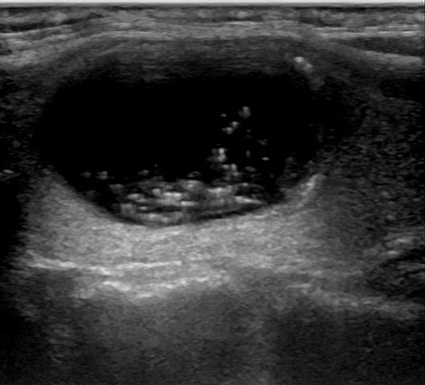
Grey-scale thyroid ultrasound image.
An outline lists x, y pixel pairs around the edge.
The nodule is at [2, 119, 17, 164, 62, 202, 113, 226, 165, 233, 281, 220, 332, 197, 374, 146, 379, 97, 344, 61, 288, 38, 112, 36, 64, 50, 9, 98]. Needle biopsy: benign.